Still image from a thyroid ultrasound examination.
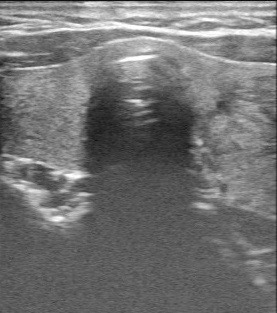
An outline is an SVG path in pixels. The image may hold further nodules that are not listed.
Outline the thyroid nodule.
M9 155V168L24 185L36 195L45 207L40 213L58 219L82 217L91 205L92 186L85 178L29 157Z
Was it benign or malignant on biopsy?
Cytology from needle biopsy was benign.